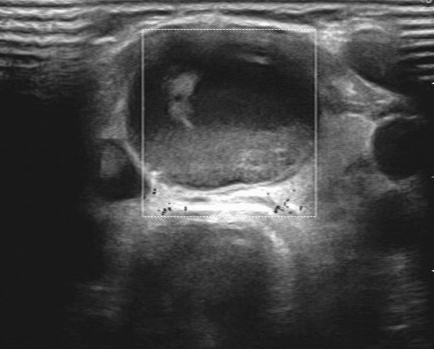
Ultrasound image of the thyroid gland.
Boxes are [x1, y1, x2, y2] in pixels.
A thyroid nodule, benign on biopsy, at [124, 25, 336, 188]. It spans about half of the image width.